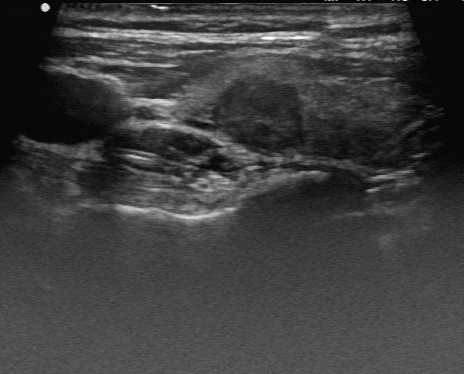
Neck ultrasound showing the thyroid, grey scale.
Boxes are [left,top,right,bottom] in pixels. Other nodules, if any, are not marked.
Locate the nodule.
[213,74,307,160]
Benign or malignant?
Malignant.